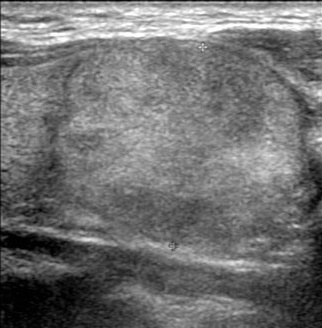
Grey-scale thyroid ultrasound image.
Calipers have been placed.
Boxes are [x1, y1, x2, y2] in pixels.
Location: [45, 43, 321, 255]
Cytology: benign